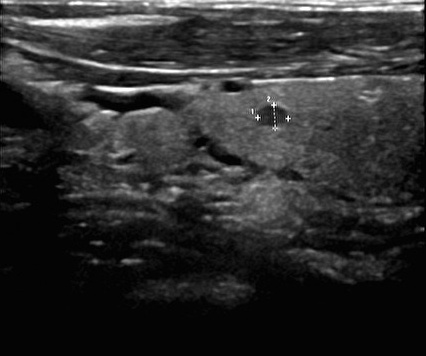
B-mode ultrasound of the thyroid.
Calipers have been placed.
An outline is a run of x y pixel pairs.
A small thyroid nodule at 258 110 255 118 259 124 272 130 283 129 291 122 292 113 285 106 279 103 268 104, recorded as malignant.